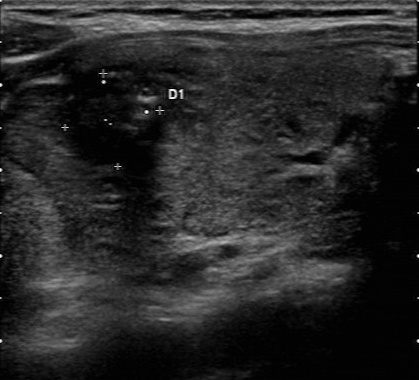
Grey-scale thyroid ultrasound image.
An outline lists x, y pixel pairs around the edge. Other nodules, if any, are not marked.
{"nodules": [{"outline": [71, 78, 55, 113, 64, 145, 69, 151, 94, 167, 132, 169, 145, 173, 154, 168, 169, 111, 165, 91, 151, 71, 130, 62, 107, 62]}], "biopsy": "malignant"}